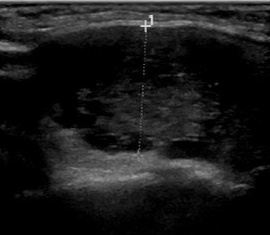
Neck ultrasound showing the thyroid, grey scale.
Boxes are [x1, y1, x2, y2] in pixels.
Thyroid nodule: [27, 24, 270, 178].